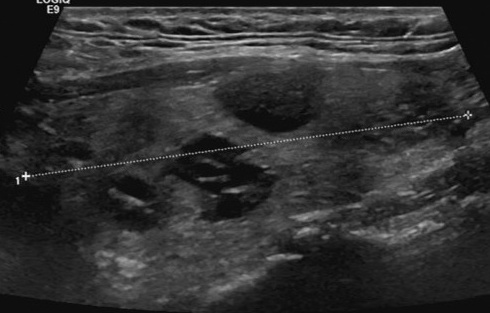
Grey-scale thyroid ultrasound image.
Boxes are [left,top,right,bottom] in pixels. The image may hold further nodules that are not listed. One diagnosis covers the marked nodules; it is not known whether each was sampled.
Three nodules are marked, from left to right: [97,178,163,232]; [171,137,268,222]; [215,73,321,134]. The diagnosis recorded for this image is benign.